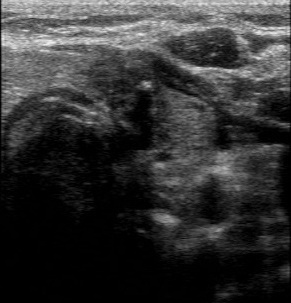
Thyroid sonogram, B-mode.
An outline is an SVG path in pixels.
Nodule: M74 67L70 76L79 90L116 116L132 115L146 121L167 122L174 114L159 58L151 54L102 44L93 50L88 60Z
Biopsy result: malignant